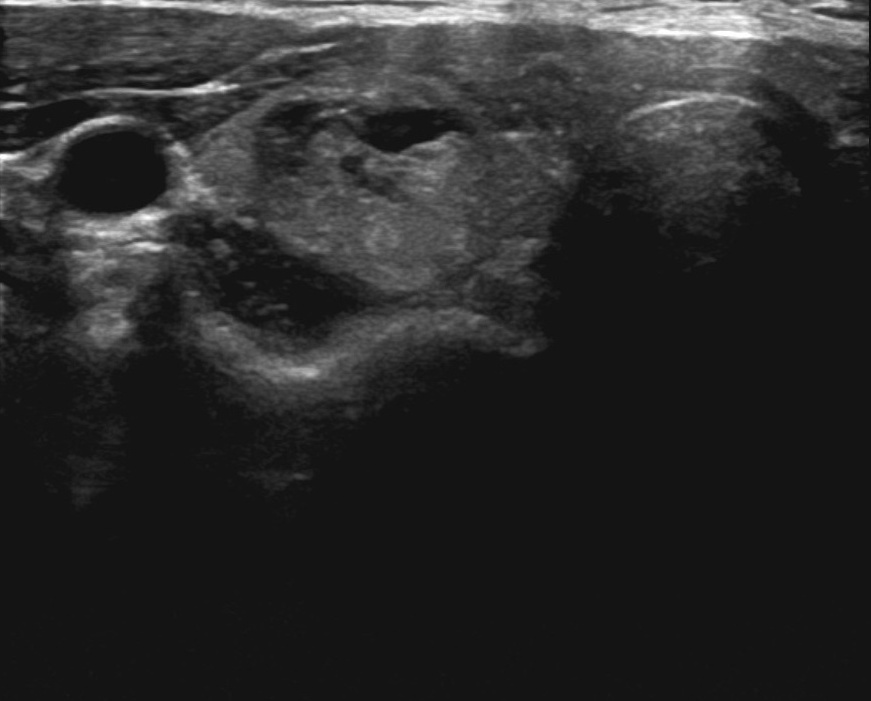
Thyroid sonogram, B-mode.
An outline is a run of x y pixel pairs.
Nodule: 238 139 236 178 249 217 369 307 420 307 524 269 551 230 566 187 566 167 551 147 509 124 475 93 440 80 297 88 259 111
Biopsy result: benign